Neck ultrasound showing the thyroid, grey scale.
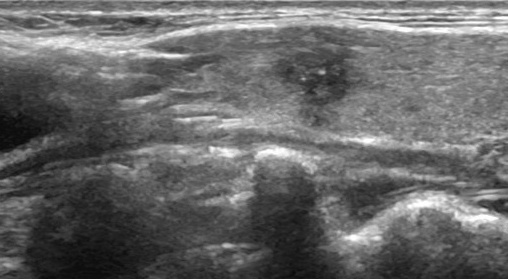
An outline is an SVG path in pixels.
Ultrasound: The nodule is at M274 57L268 67L269 78L280 83L289 94L299 95L296 101V119L299 123L319 131L339 132L345 124L343 113L348 98L362 93L369 84L370 70L364 65L368 53L345 42L329 39Z.
Biopsy: malignant.